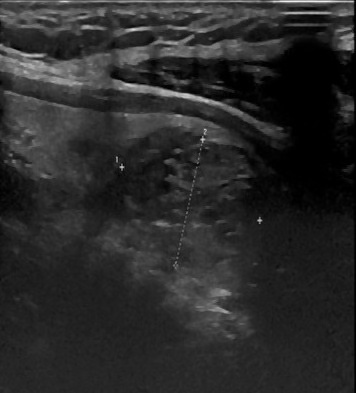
Still image from a thyroid ultrasound examination.
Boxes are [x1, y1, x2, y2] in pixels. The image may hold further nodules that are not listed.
{"nodules": [{"box": [118, 125, 264, 279]}], "biopsy": "benign"}